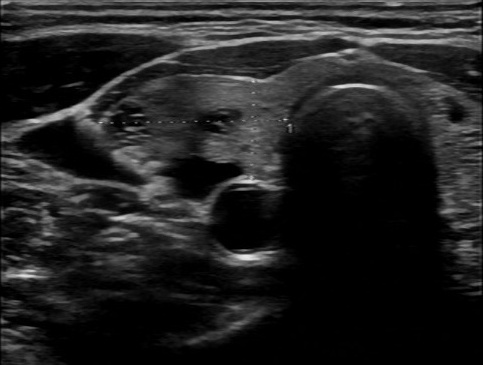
Still image from a thyroid ultrasound examination.
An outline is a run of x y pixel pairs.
Findings: There is a thyroid nodule at 99 121 111 138 138 157 178 197 203 200 227 183 263 176 280 152 287 119 273 87 263 76 169 74 142 83 107 107.
Cytology: benign.